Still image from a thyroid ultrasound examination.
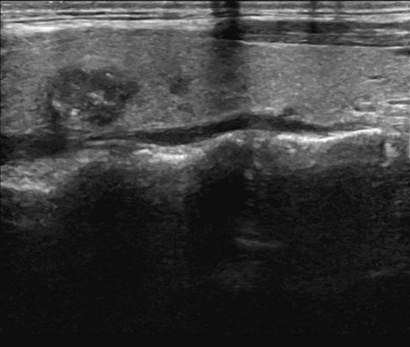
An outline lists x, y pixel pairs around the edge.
A focal thyroid nodule is seen at [40, 86, 37, 111, 47, 125, 57, 130, 74, 133, 106, 128, 119, 121, 124, 102, 139, 89, 107, 68, 102, 67, 94, 70, 78, 62, 57, 68]. Needle biopsy: malignant.